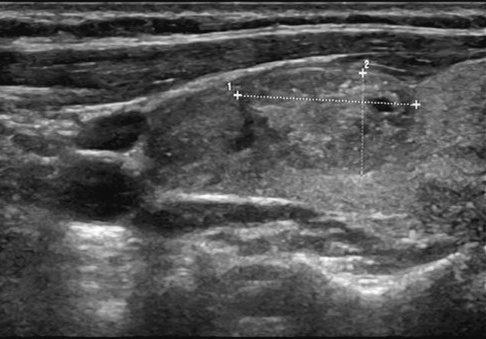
Neck ultrasound showing the thyroid, grey scale.
Calipers are visible.
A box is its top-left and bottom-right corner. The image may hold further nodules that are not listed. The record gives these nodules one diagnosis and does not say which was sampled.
There are two marked nodules (left to right): (241, 60), (415, 175); (413, 177), (486, 235). One diagnosis is recorded for this image: benign.